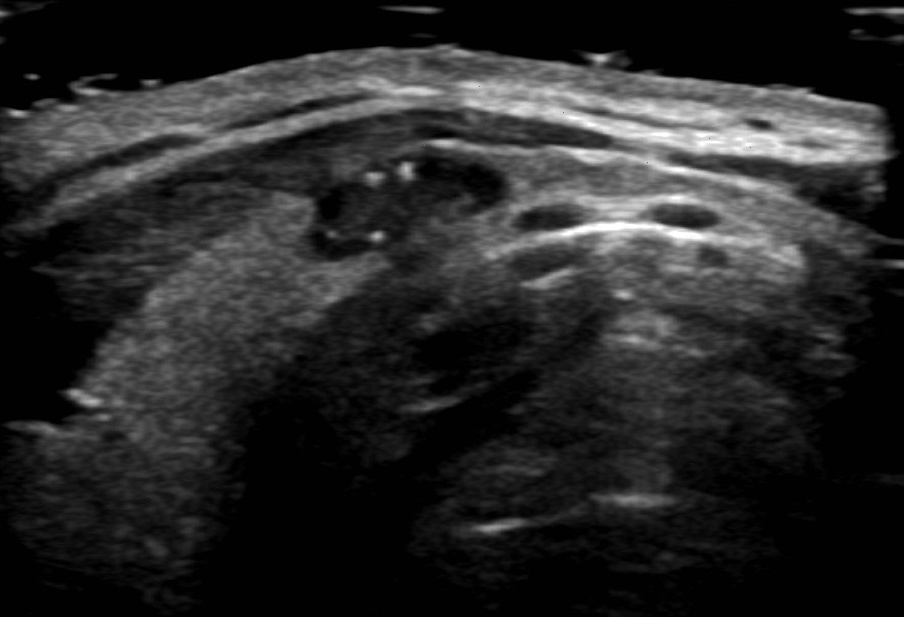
B-mode thyroid ultrasound.
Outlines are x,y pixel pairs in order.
Location: [514,181,504,164,476,152,427,143,400,147,332,177,314,195,315,216,304,233,300,251,310,263,350,263,483,212,507,198]
Cytology: malignant